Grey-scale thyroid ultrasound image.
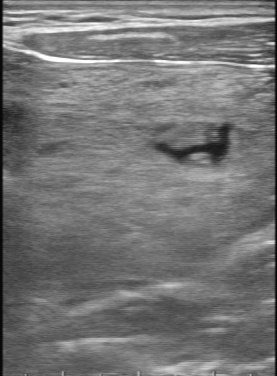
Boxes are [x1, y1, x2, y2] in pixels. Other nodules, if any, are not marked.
{"nodules": [{"box": [153, 122, 231, 166]}], "biopsy": "benign"}